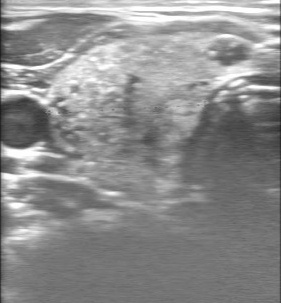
B-mode thyroid ultrasound.
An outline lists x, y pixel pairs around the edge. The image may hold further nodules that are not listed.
{"nodules": [{"outline": [50, 87, 42, 110, 55, 148, 81, 156, 89, 164, 124, 167, 151, 159, 187, 158, 213, 80, 158, 67, 105, 67]}], "biopsy": "malignant"}